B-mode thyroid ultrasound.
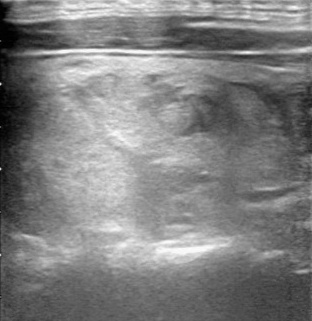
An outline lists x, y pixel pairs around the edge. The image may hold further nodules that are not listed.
{"nodules": [{"outline": [52, 65, 49, 84, 65, 113, 112, 161, 152, 181, 231, 207, 286, 202, 312, 182, 311, 82, 138, 68, 90, 57]}], "biopsy": "benign"}